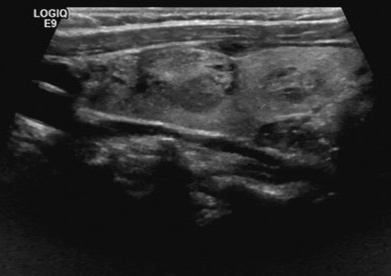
Grey-scale thyroid ultrasound image.
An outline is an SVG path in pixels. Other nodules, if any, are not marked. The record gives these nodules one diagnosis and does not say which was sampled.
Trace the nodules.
Three nodules are marked, from left to right: M142 72L140 92L145 99L158 105L175 107L188 112H205L216 109L229 101L237 88L235 70L230 63L206 54L182 52L175 56L152 58Z; M325 141L321 126L310 114L297 116L288 120L269 124L259 134L257 139L268 147L288 152H309L317 150Z; M263 89L272 100L292 103L319 90V77L311 68L288 67L268 76Z.
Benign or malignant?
The diagnosis recorded for this image is benign.